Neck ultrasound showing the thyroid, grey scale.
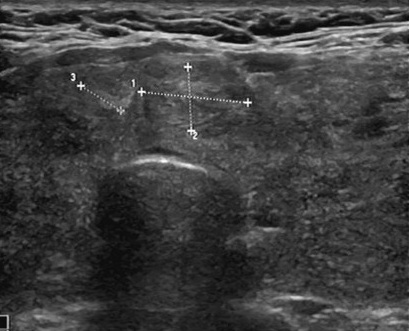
Calipers have been placed.
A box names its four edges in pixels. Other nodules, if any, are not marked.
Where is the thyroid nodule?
left=69, top=49, right=251, bottom=133
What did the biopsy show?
Benign.